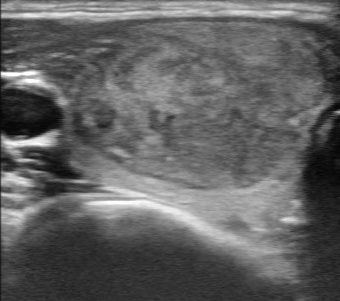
B-mode thyroid ultrasound.
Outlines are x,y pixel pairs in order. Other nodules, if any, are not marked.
Ultrasound: There is a thyroid nodule at [121,26,76,95,84,132,127,167,195,186,242,191,262,180,289,154,321,97,322,48,278,19,162,17]. Its width is about three quarters of the image's.
Biopsy: benign.